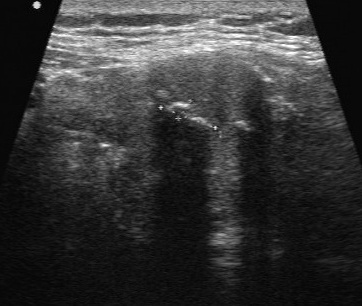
Neck ultrasound showing the thyroid, grey scale.
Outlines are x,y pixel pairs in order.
Biopsy-proven benign nodule at [159,104,159,108,164,115,168,118,173,120,179,125,185,126,197,131,207,132,211,135,220,135,222,129,220,125,208,113,191,101,167,96].